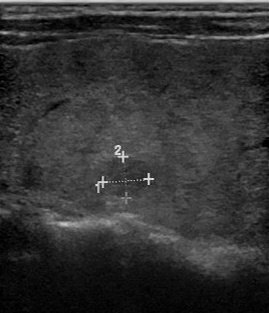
Thyroid sonogram, B-mode.
Calipers are visible.
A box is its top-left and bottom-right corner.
Finding: The nodule is at (102, 157), (152, 199).
Biopsy outcome: benign.